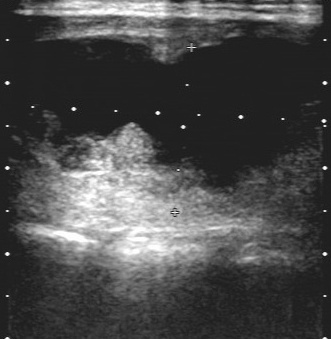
Thyroid sonogram, B-mode.
Calipers have been placed.
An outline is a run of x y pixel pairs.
Ultrasound: A nodule is marked at 319 66 305 41 284 30 201 41 68 34 29 43 16 75 16 105 27 134 45 141 71 169 109 167 128 175 163 170 226 190 319 134.
Biopsy: benign.